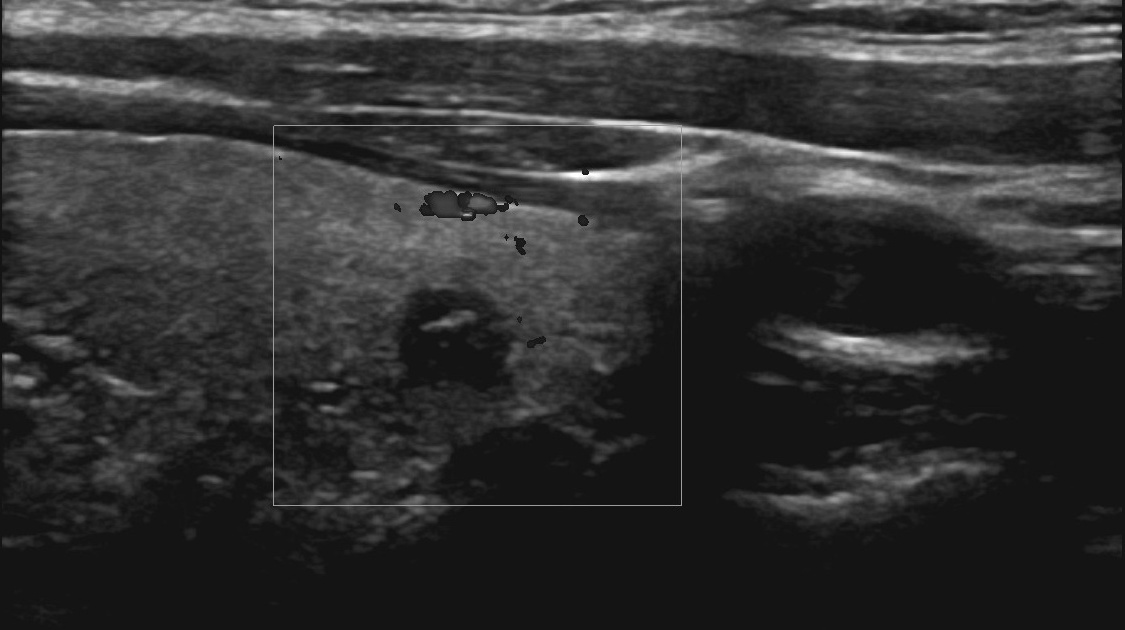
Still image from a thyroid ultrasound examination.
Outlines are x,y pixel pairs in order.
A focal thyroid nodule is seen at [405,294,395,316,393,340,397,362,406,373,423,381,474,394,493,391,510,372,509,339,502,302,489,287,465,279,439,279]. Its width is about a tenth of the image's. Biopsy result: benign.